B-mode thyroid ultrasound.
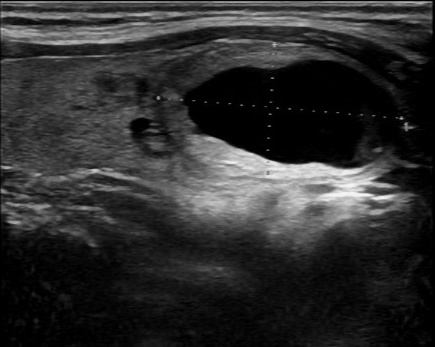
The image carries calipers.
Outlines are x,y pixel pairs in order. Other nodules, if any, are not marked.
A focal thyroid nodule is seen at [404,113,389,88,329,39,264,48,231,42,162,56,127,84,122,118,142,153,219,175,282,175,341,184,368,178,397,155]. It was benign on biopsy.